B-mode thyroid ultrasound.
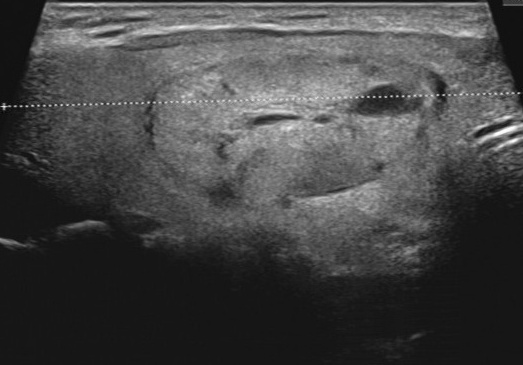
Calipers are visible.
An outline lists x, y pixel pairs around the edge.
The nodule is at [450, 86, 439, 71, 388, 54, 244, 52, 177, 69, 139, 102, 161, 179, 226, 211, 291, 211, 297, 202, 379, 179, 416, 150, 450, 108]. Needle biopsy: benign.